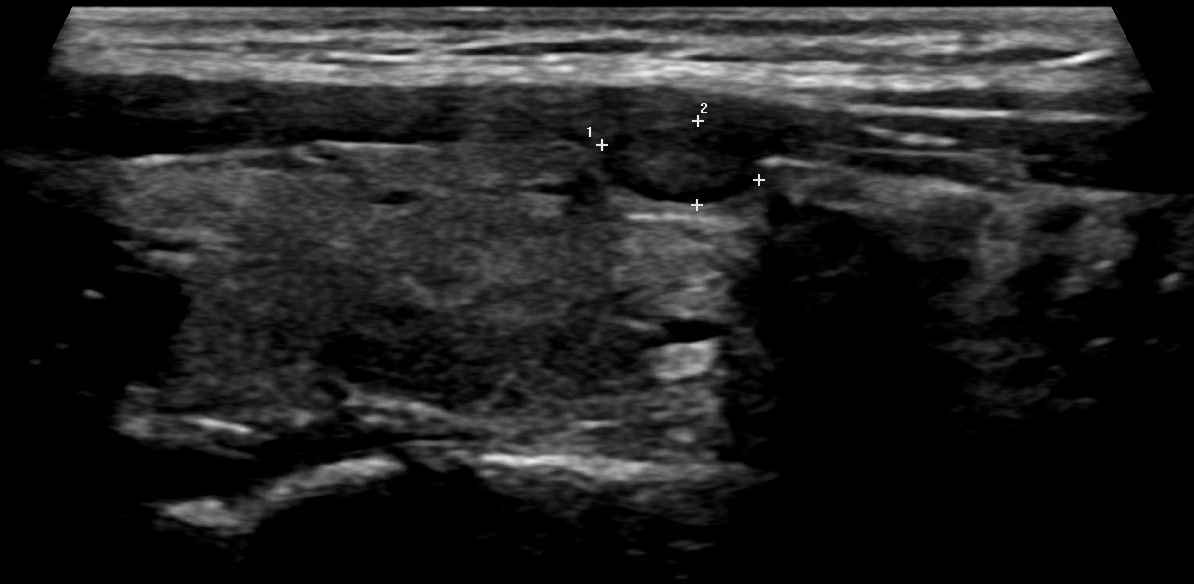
Thyroid sonogram, B-mode.
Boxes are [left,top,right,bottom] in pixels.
Biopsy-proven malignant nodule at [599,126,756,205]. Its width is about an eighth of the image's.